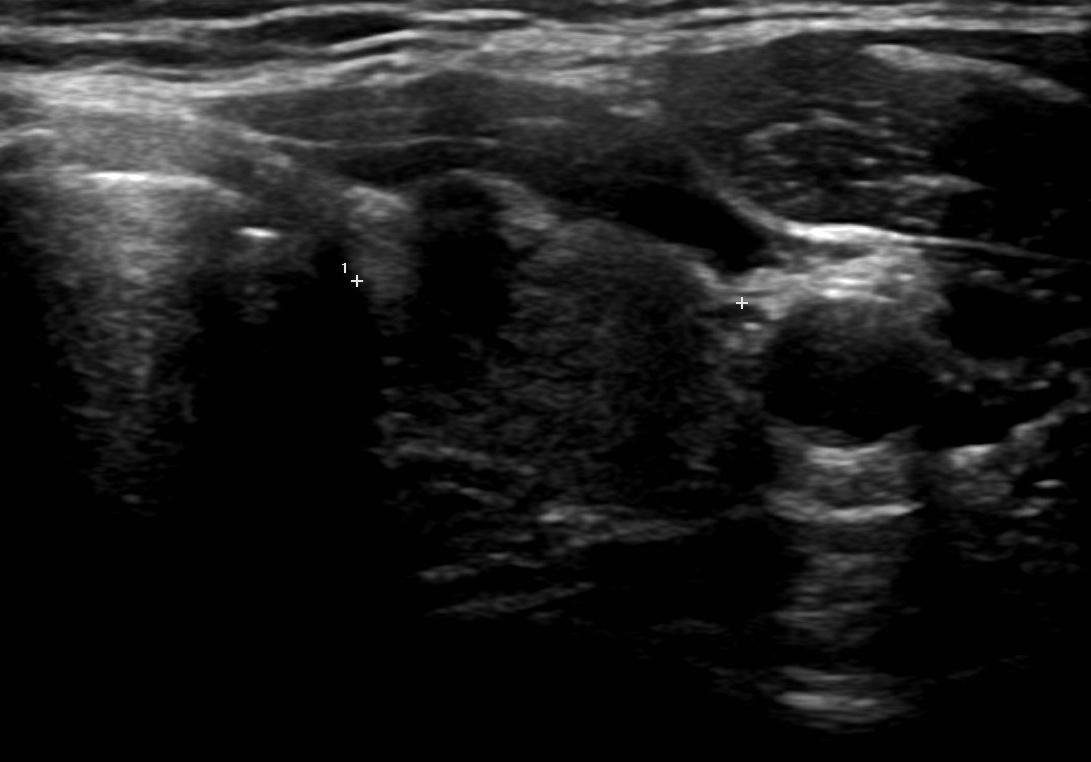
Neck ultrasound showing the thyroid, grey scale.
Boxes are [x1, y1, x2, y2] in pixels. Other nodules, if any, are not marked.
{"nodules": [{"box": [398, 173, 542, 429]}], "biopsy": "malignant"}